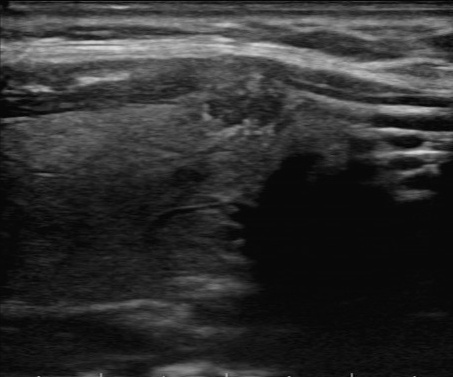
Still image from a thyroid ultrasound examination.
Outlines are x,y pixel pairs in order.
nodule: [201,107,203,116,215,125,235,127,258,144,294,132,296,111,292,91,267,80,250,78,229,90,215,93]
biopsy: malignant